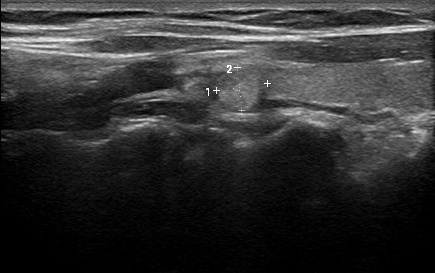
Grey-scale thyroid ultrasound image.
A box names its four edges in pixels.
A focal thyroid nodule is seen at left=214, top=63, right=268, bottom=113. Malignant on needle biopsy.